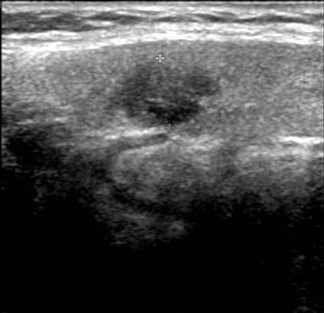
B-mode thyroid ultrasound.
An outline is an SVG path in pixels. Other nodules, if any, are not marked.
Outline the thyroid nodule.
M102 102L111 116L122 124L147 130L175 132L194 126L215 107L224 93L215 77L204 68L175 56L143 52L119 68Z
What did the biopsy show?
Malignant.